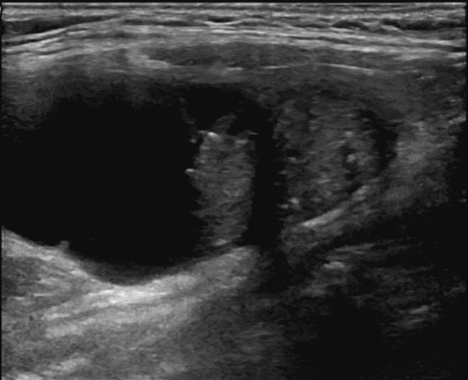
Grey-scale thyroid ultrasound image.
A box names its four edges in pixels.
The nodule is at left=0, top=74, right=397, bottom=286. Cytology from needle biopsy was malignant.